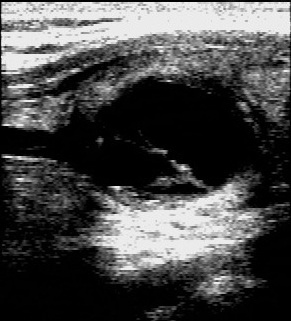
Still image from a thyroid ultrasound examination.
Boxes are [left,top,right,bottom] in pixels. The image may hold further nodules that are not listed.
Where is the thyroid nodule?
[60,42,265,209]
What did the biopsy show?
Needle biopsy: benign.